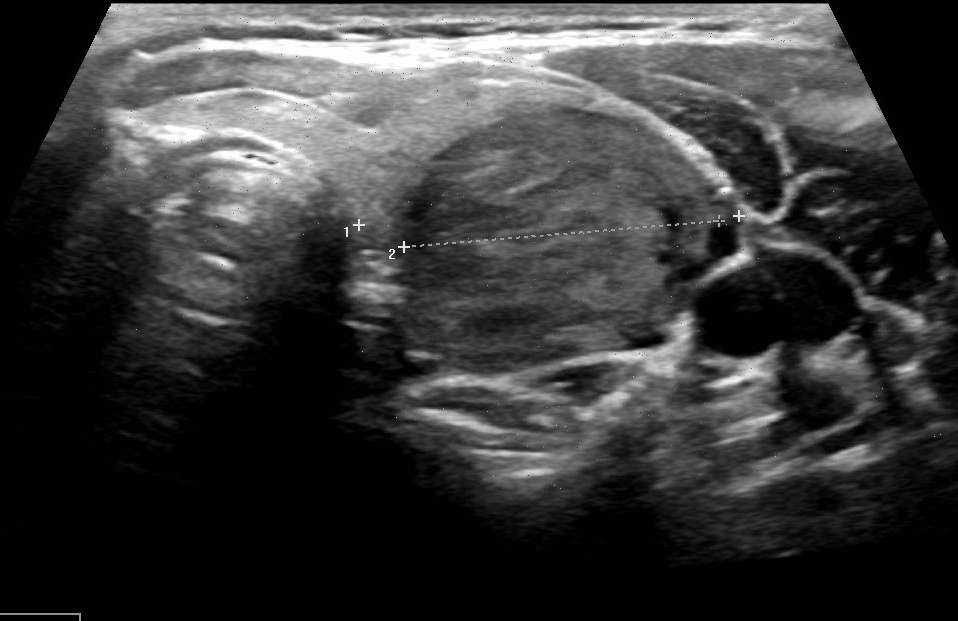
Grey-scale thyroid ultrasound image.
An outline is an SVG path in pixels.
Location: M744 221L667 141L596 113L531 110L468 135L403 193L395 214L396 305L427 357L501 370L650 345L672 336L683 301L736 246Z
Cytology: benign